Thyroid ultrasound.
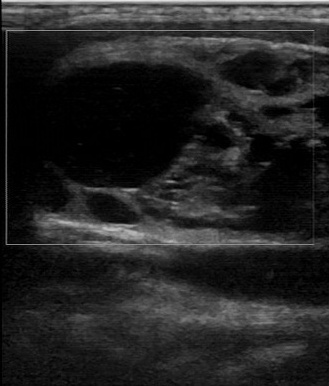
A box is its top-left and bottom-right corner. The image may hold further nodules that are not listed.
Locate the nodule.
(21, 37), (329, 237)
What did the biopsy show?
Needle biopsy: benign.